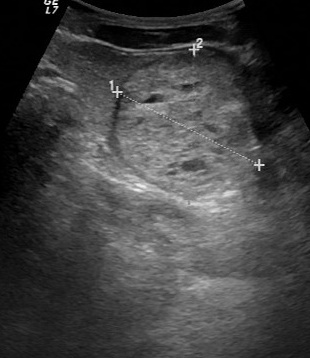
Still image from a thyroid ultrasound examination.
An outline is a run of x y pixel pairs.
A thyroid nodule, benign on biopsy, at 215 45 163 50 135 65 121 81 108 115 106 144 118 164 135 179 186 201 204 201 239 187 256 176 266 161 244 66 233 53.